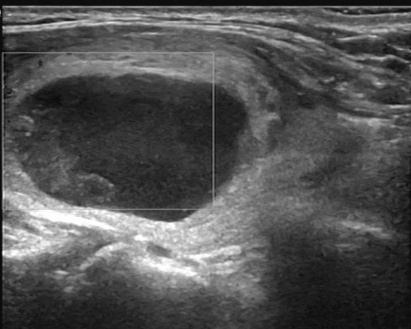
Thyroid ultrasound.
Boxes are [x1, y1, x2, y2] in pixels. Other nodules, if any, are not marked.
{"nodules": [{"box": [13, 73, 246, 222]}], "biopsy": "benign"}